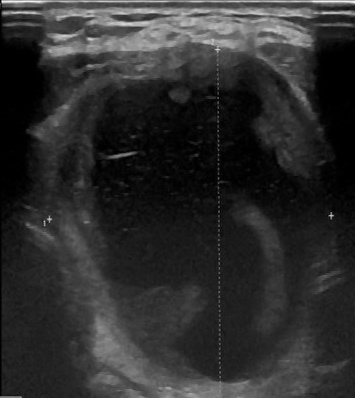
Thyroid sonogram, B-mode.
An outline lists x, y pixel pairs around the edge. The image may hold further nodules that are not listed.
{"nodules": [{"outline": [108, 58, 82, 79, 58, 132, 50, 221, 59, 252, 114, 336, 156, 381, 236, 382, 280, 369, 326, 302, 338, 249, 333, 163, 301, 96, 279, 68, 244, 49, 187, 42]}], "biopsy": "benign"}